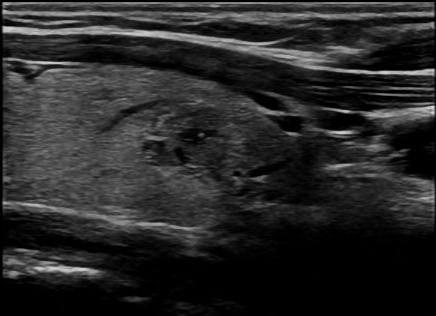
Still image from a thyroid ultrasound examination.
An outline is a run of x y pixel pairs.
Thyroid nodule: 138 133 136 152 143 170 198 193 214 194 230 189 243 173 253 148 243 124 197 103 181 103 168 107 147 121. It was benign on biopsy.